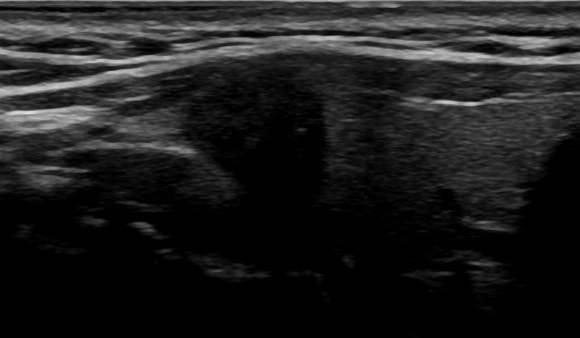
B-mode thyroid ultrasound.
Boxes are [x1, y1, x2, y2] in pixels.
Ultrasound: Thyroid nodule: [177, 86, 332, 169].
Biopsy: malignant.